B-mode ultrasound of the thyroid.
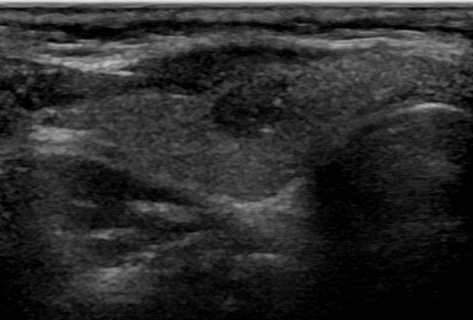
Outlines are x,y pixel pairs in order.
A nodule is marked at [240,70,212,98,210,106,212,129,236,140,264,141,270,139,280,131,293,106,296,92,295,77,289,71,280,69,249,68]. Its width is about a sixth of the image's. Benign on needle biopsy.